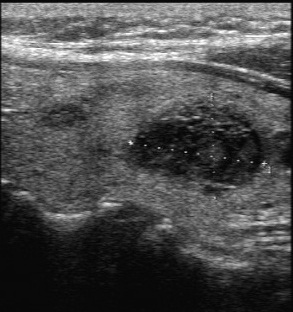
Neck ultrasound showing the thyroid, grey scale.
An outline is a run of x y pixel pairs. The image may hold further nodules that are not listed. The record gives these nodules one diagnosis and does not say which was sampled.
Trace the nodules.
Two nodules are marked, from left to right: 33 128 45 132 65 132 82 129 86 127 93 116 84 107 74 102 43 102 40 103 37 109; 112 154 162 185 209 205 241 191 255 189 272 163 273 148 267 133 250 112 215 95 194 93 170 96 144 108 131 136 120 141.
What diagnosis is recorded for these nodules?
One diagnosis is recorded for this image: malignant.